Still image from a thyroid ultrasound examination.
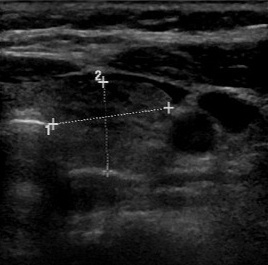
Calipers have been placed.
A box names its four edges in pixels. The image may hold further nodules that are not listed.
A nodule is marked at left=47, top=72, right=176, bottom=172. Its width is about half of the image's. Cytology from needle biopsy was benign.